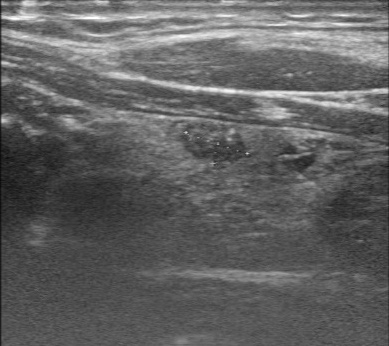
Neck ultrasound showing the thyroid, grey scale.
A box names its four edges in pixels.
A nodule is marked at left=178, top=117, right=257, bottom=169. Cytology from needle biopsy was benign.